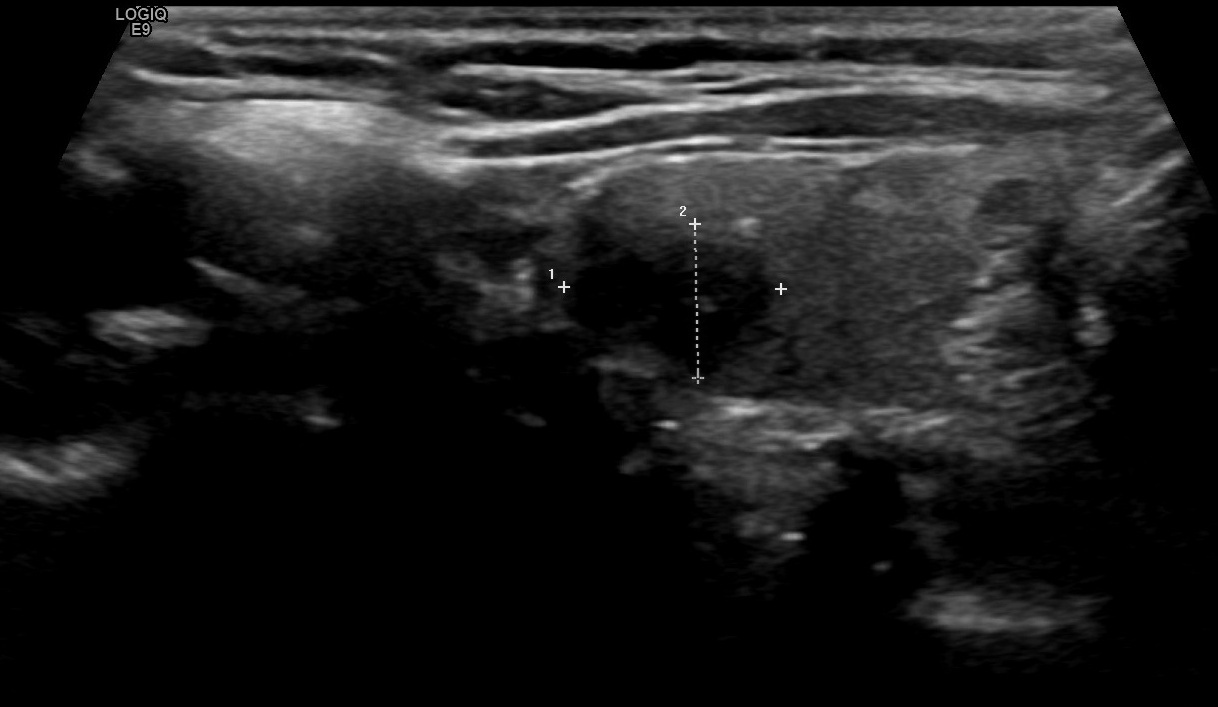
B-mode ultrasound of the thyroid.
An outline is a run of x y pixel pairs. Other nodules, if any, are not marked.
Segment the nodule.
580 264 572 278 574 343 592 359 658 373 684 373 705 382 729 376 761 342 769 326 772 300 758 257 720 234 667 234 621 242
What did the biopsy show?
Benign.